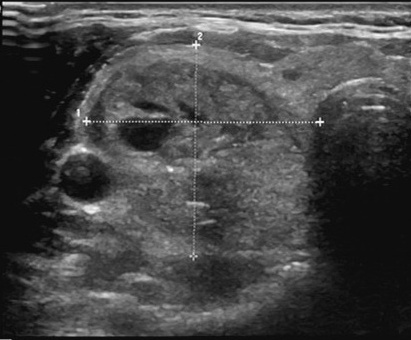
Thyroid sonogram, B-mode.
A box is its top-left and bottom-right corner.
The nodule is at (85, 50), (314, 257). Its width is about three fifths of the image's. Cytology from needle biopsy was benign.